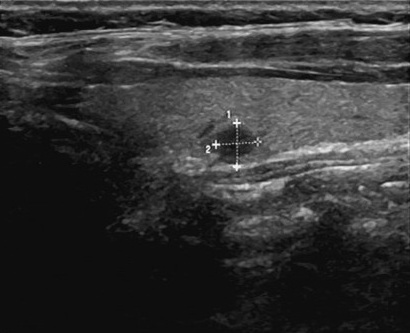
Thyroid sonogram, B-mode.
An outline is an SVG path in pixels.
Ultrasound: There is a thyroid nodule at M212 127L208 140L212 150L226 163L239 164L264 143L261 144L255 134L239 121H225Z.
Biopsy: malignant.